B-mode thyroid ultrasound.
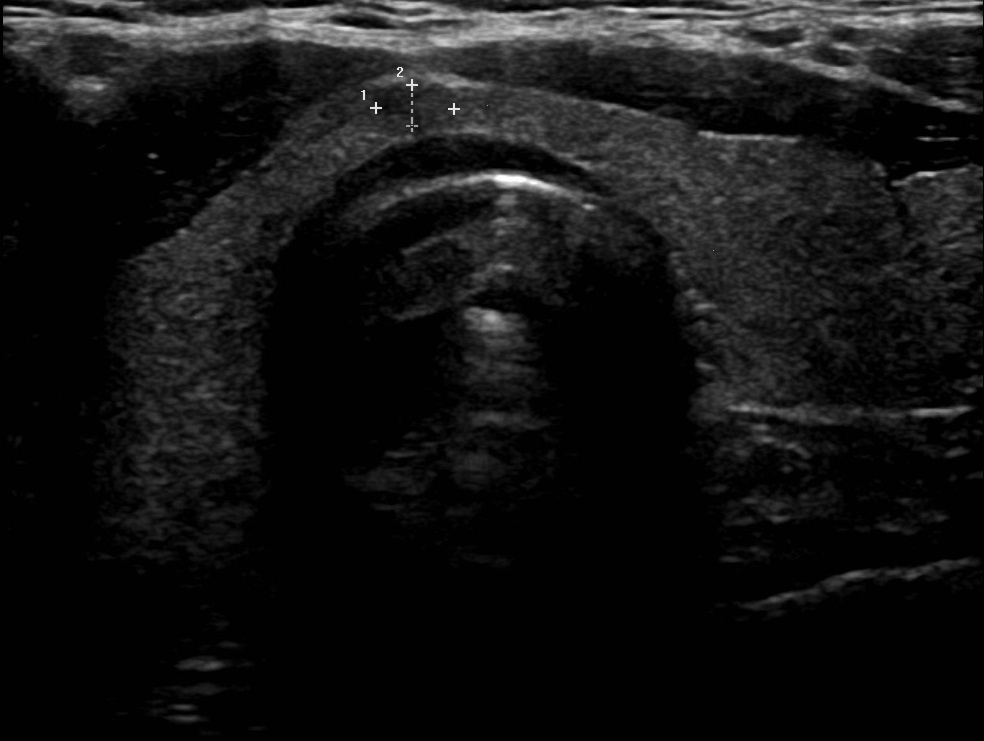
Calipers are visible.
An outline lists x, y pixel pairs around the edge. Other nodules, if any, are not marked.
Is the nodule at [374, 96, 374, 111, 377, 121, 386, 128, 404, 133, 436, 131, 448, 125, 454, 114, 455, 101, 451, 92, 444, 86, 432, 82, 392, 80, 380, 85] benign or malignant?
Recorded diagnosis: malignant.